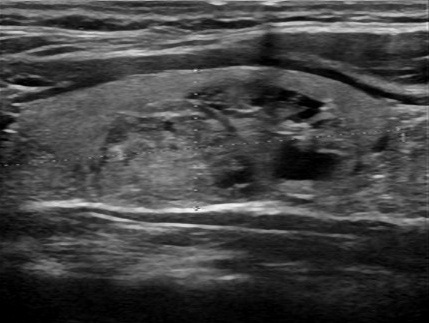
Thyroid sonogram, B-mode.
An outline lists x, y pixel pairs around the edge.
Benign nodule (needle biopsy): [360, 143, 339, 102, 291, 79, 237, 74, 195, 88, 120, 97, 102, 118, 85, 181, 111, 205, 130, 209, 323, 195, 354, 177].